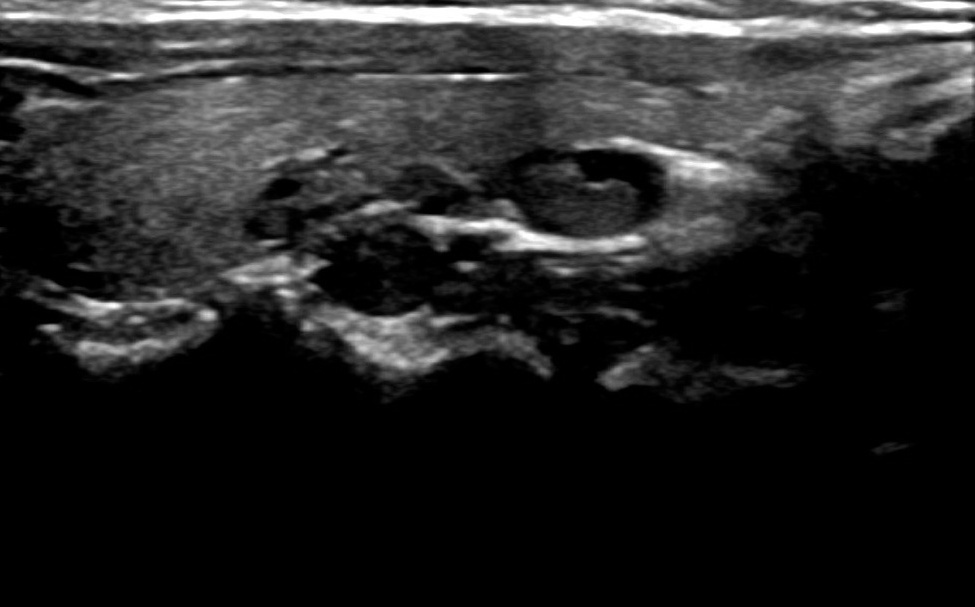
B-mode thyroid ultrasound.
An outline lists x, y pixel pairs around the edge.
There is a thyroid nodule at [389, 167, 375, 149, 354, 139, 298, 133, 253, 160, 259, 171, 243, 200, 245, 226, 261, 240, 323, 228, 366, 205, 381, 187]. It was malignant on biopsy.